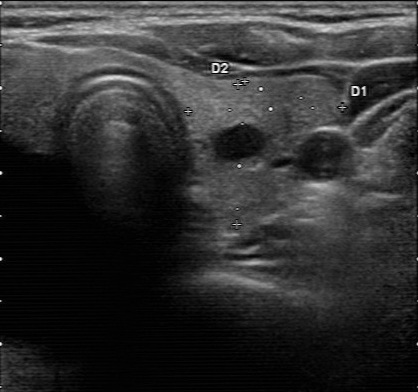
Thyroid sonogram, B-mode.
Calipers are visible.
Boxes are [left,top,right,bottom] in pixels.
A focal thyroid nodule is seen at [209,123,268,164]. Needle biopsy: benign.